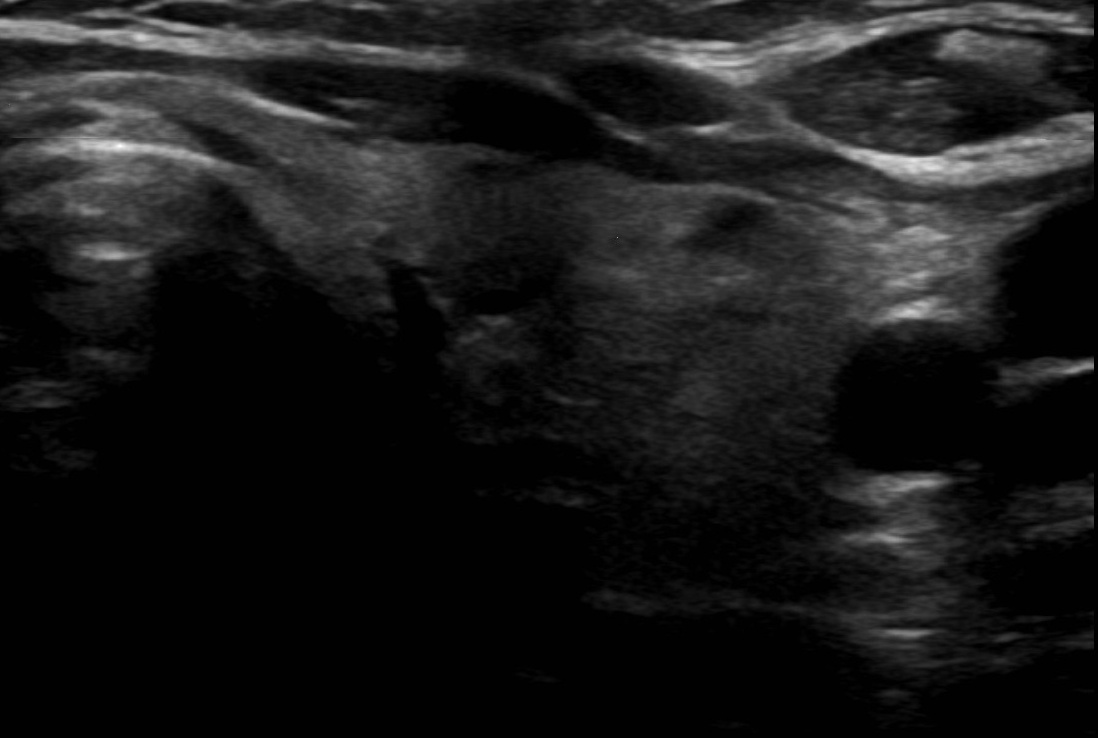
Thyroid sonogram, B-mode.
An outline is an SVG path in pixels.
Location: M598 285L563 243L541 232L510 236L456 258L429 247H398L381 256L377 286L381 304L373 320L382 334L448 361L492 348L572 357L598 303Z
Cytology: malignant